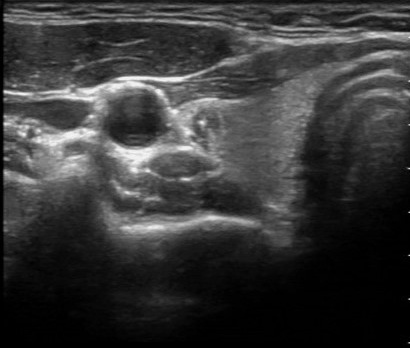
B-mode thyroid ultrasound.
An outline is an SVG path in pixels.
Thyroid nodule: M203 105L191 116L188 125L193 132L190 138L199 144L206 151L211 153L209 133L211 132L217 135L221 126L219 107L217 106Z. It is recorded as benign.